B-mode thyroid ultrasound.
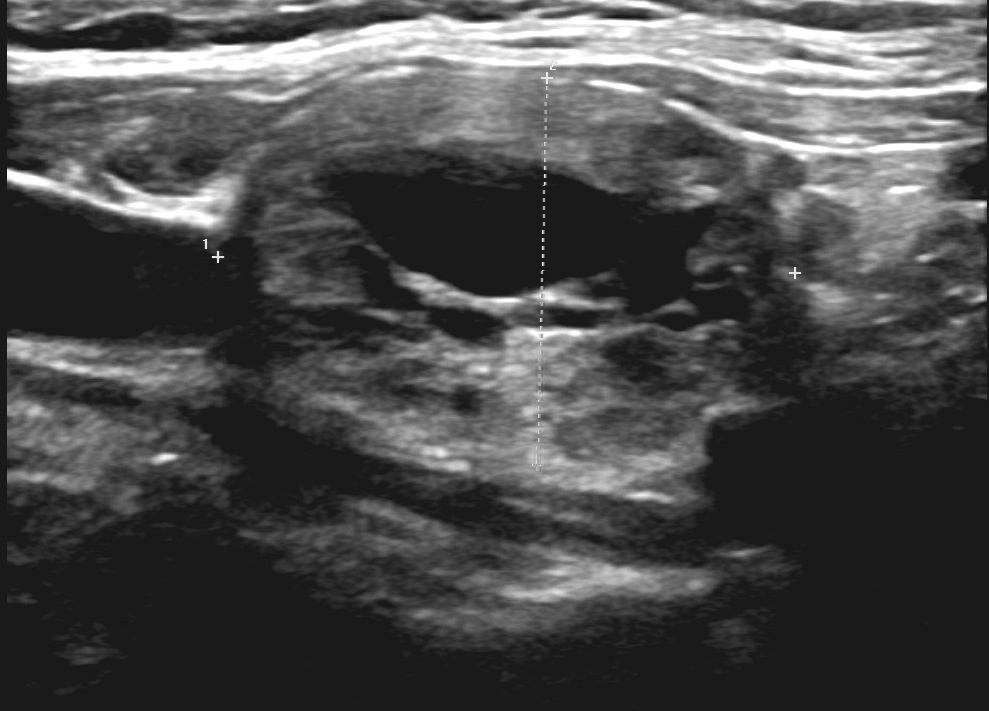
The image carries calipers.
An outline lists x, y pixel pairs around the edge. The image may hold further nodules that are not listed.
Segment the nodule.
[244, 151, 220, 246, 240, 302, 337, 379, 521, 464, 630, 462, 686, 445, 786, 339, 798, 243, 782, 210, 710, 131, 607, 71, 364, 62]
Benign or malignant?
Cytology from needle biopsy was benign.